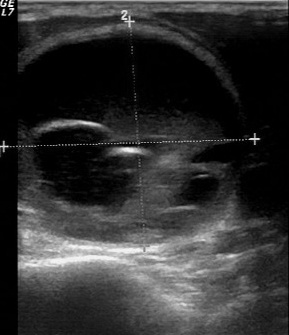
Neck ultrasound showing the thyroid, grey scale.
The image carries calipers.
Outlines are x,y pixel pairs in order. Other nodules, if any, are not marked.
Biopsy-proven benign nodule at [21,57,13,72,14,209,80,242,146,247,216,224,234,202,245,106,219,64,182,42,135,30,56,40].